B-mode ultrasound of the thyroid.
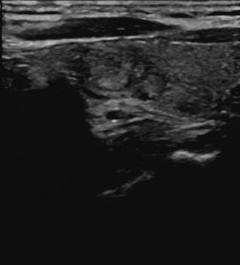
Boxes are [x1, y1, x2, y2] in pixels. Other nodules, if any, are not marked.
{"nodules": [{"box": [78, 37, 171, 103]}], "biopsy": "benign"}